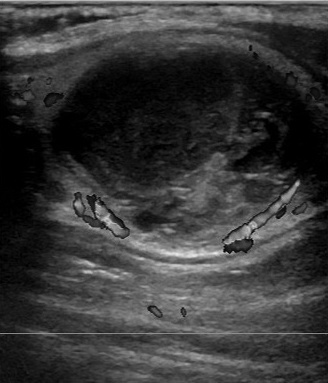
Ultrasound image of the thyroid gland.
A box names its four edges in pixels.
A focal thyroid nodule is seen at left=35, top=46, right=328, bottom=265. Biopsy result: benign.